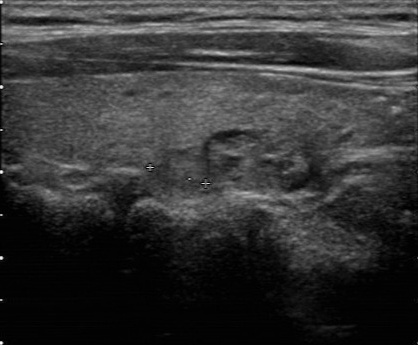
B-mode ultrasound of the thyroid.
Calipers have been placed.
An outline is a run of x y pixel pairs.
A nodule is marked at 332 178 324 167 324 157 307 141 268 125 209 130 197 146 162 150 148 171 148 176 162 187 200 195 231 188 266 195 294 195 307 191 324 194. Cytology from needle biopsy was benign.